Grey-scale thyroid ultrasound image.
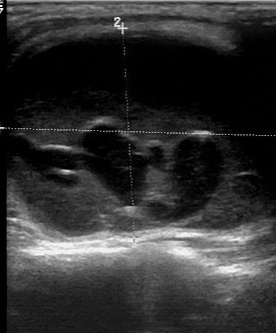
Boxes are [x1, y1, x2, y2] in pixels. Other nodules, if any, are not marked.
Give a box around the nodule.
[5, 32, 276, 236]
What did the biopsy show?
Needle biopsy: benign.